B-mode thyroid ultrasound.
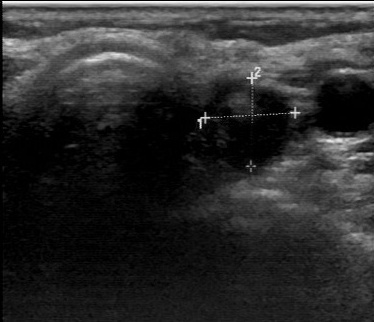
Calipers have been placed.
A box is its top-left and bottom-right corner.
Nodule: (202, 82), (295, 174)
Biopsy result: benign